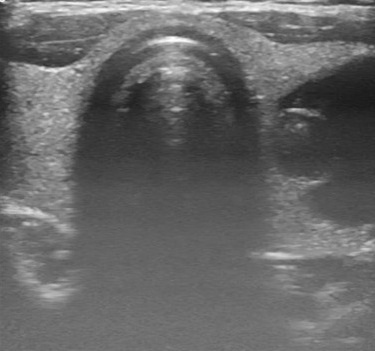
B-mode ultrasound of the thyroid.
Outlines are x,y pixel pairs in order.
A nodule is marked at [369,51,338,59,290,83,277,97,270,118,271,158,288,190,313,221,343,232,375,229,375,53]. Needle biopsy: benign.